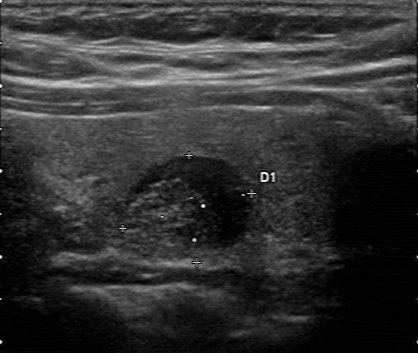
Thyroid sonogram, B-mode.
Calipers have been placed.
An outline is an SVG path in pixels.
Finding: A focal thyroid nodule is seen at M244 178L231 166L202 154L182 153L165 158L134 179L128 188L119 220L122 235L130 247L146 259H201L237 245L250 227L252 194Z.
Biopsy outcome: benign.